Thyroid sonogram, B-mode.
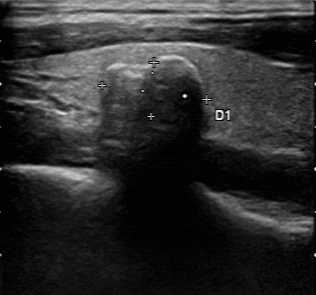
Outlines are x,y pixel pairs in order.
nodule: [102,69,100,88,104,104,113,117,192,135,207,129,204,86,196,67,188,59,166,55,150,65,115,63]
biopsy: benign